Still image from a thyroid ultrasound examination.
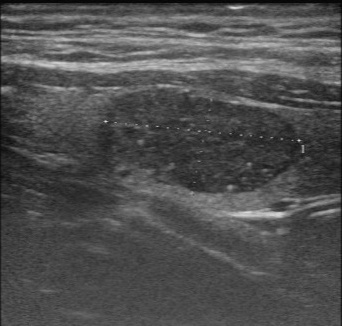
The image carries calipers.
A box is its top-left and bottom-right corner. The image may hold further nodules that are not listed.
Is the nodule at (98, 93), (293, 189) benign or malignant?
It was benign on biopsy.